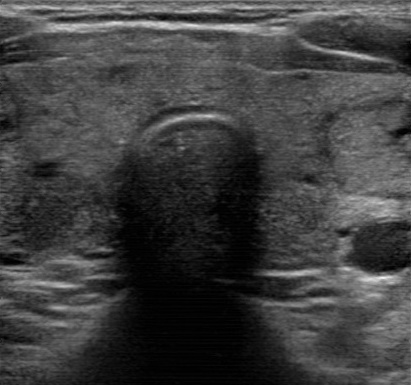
Still image from a thyroid ultrasound examination.
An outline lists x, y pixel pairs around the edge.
Thyroid nodule: [411, 101, 348, 108, 331, 115, 323, 131, 323, 146, 331, 175, 338, 184, 395, 198, 411, 198]. It was benign on biopsy.